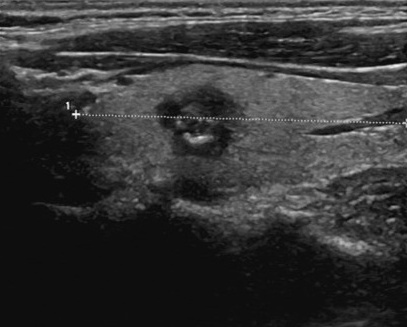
Thyroid sonogram, B-mode.
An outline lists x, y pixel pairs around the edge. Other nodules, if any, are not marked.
Ultrasound: The nodule is at [220, 75, 180, 83, 164, 92, 152, 106, 154, 122, 166, 142, 169, 154, 194, 166, 214, 163, 232, 145, 247, 138, 250, 130, 251, 114, 248, 102, 233, 95, 222, 84].
Biopsy: malignant.